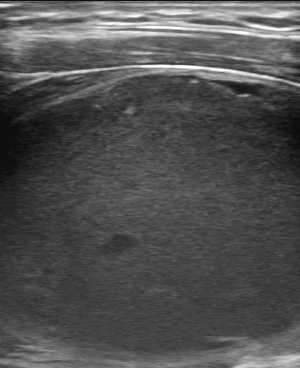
Still image from a thyroid ultrasound examination.
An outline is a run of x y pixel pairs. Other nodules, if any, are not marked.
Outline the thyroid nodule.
0 93 0 322 47 345 124 362 192 360 300 328 300 94 160 67 51 75
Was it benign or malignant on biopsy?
Benign.